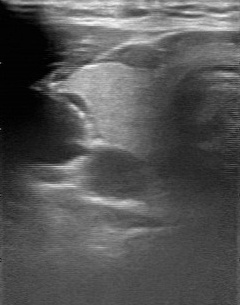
Grey-scale thyroid ultrasound image.
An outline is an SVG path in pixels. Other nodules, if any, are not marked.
The nodule is at M84 61V63H116L127 67L132 72L158 74L167 72L170 68V51L165 46L144 40H126L102 49Z. Cytology from needle biopsy was benign.